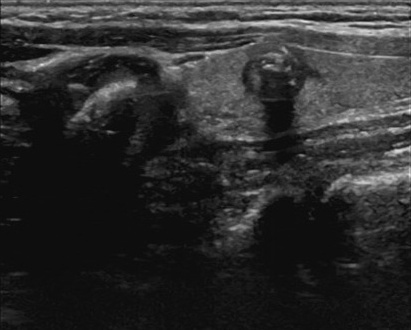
Still image from a thyroid ultrasound examination.
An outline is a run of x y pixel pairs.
Thyroid nodule: 239 71 239 85 242 94 258 101 292 101 300 97 306 84 314 82 323 85 327 82 302 53 271 40 251 48 244 58. Biopsy result: malignant.